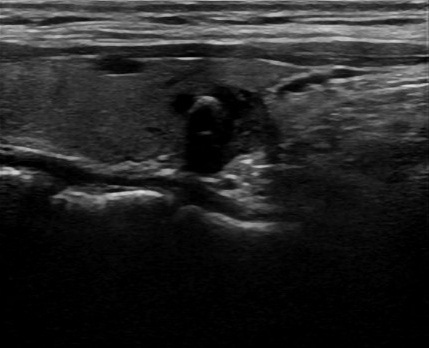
B-mode ultrasound of the thyroid.
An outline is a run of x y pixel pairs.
Thyroid nodule: 256 93 210 84 179 90 171 96 170 107 178 118 180 151 177 167 199 178 221 175 229 162 240 154 258 153 279 140 276 120 268 104. It spans about a quarter of the image width. Cytology from needle biopsy was malignant.